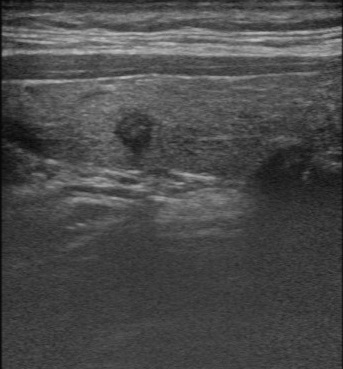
Grey-scale thyroid ultrasound image.
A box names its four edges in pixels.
The nodule is at left=115, top=111, right=157, bottom=154. Recorded diagnosis: malignant.